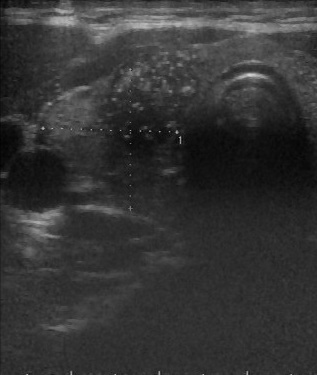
B-mode ultrasound of the thyroid.
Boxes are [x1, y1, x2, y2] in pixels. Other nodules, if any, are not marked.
{"nodules": [{"box": [98, 43, 209, 154]}], "biopsy": "malignant"}